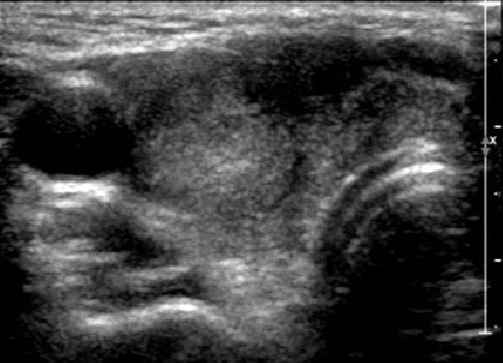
Grey-scale thyroid ultrasound image.
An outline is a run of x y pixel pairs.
Location: 223 56 152 84 139 105 125 171 133 194 199 227 239 231 263 225 287 204 303 183 309 140 280 76
Cytology: malignant